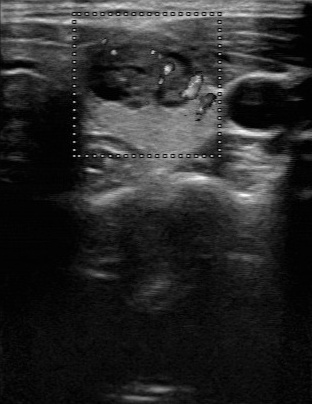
Still image from a thyroid ultrasound examination.
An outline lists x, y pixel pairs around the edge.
Ultrasound: There is a thyroid nodule at [99, 46, 89, 82, 90, 92, 95, 98, 116, 107, 152, 113, 174, 112, 188, 100, 194, 86, 193, 64, 189, 57, 161, 46, 124, 39, 108, 41]. It spans about a third of the image width.
Biopsy: benign.